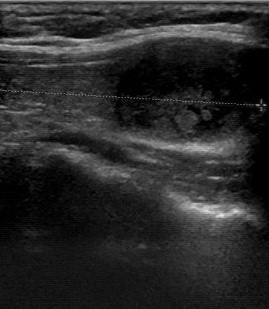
B-mode thyroid ultrasound.
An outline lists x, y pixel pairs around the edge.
There is a thyroid nodule at [95, 69, 93, 82, 98, 97, 90, 114, 108, 121, 120, 132, 148, 142, 178, 145, 267, 139, 269, 50, 225, 39, 175, 35, 120, 49]. It spans about two thirds of the image width. It was malignant on biopsy.